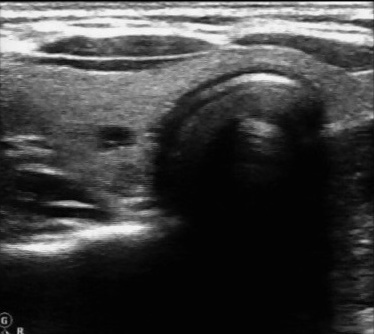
Neck ultrasound showing the thyroid, grey scale.
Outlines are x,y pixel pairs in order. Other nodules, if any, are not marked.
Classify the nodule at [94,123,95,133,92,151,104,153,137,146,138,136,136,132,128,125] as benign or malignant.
The diagnosis on record is benign.